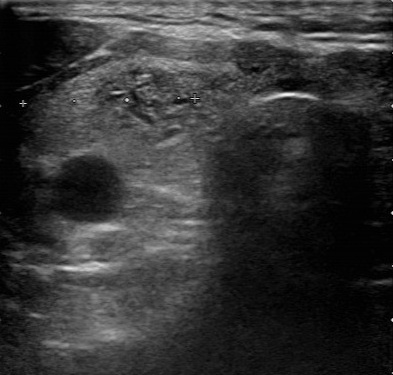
B-mode thyroid ultrasound.
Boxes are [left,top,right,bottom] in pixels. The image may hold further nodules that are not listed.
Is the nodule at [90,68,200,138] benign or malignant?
Benign.